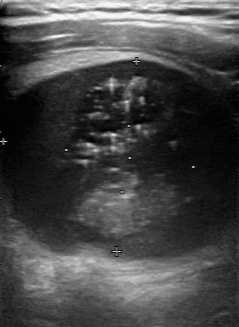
Neck ultrasound showing the thyroid, grey scale.
Calipers have been placed.
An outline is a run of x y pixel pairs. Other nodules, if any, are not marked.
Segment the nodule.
239 92 142 56 94 60 13 91 2 125 0 175 9 220 40 252 80 262 169 266 211 252 239 216
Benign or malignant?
Cytology from needle biopsy was benign.